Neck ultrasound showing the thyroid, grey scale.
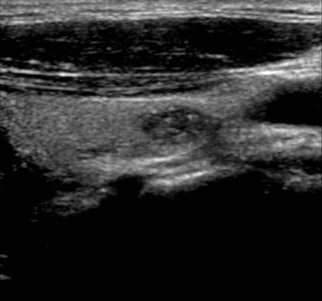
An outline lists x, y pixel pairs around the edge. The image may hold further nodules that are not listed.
There is a thyroid nodule at [130, 125, 137, 134, 151, 143, 190, 144, 214, 137, 224, 124, 224, 119, 209, 112, 183, 104, 161, 103, 138, 112]. Biopsy result: benign.